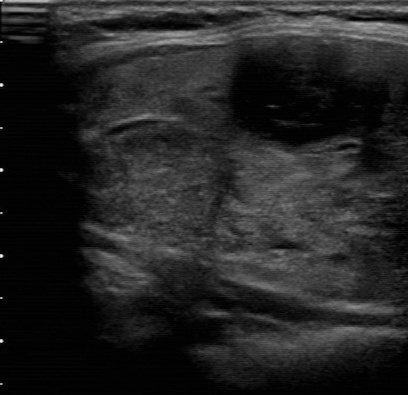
Thyroid sonogram, B-mode.
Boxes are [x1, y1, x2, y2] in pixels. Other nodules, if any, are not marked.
{"nodules": [{"box": [225, 32, 408, 151]}], "biopsy": "benign"}